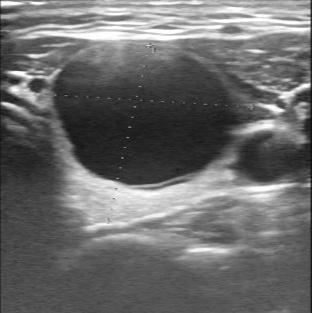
Grey-scale thyroid ultrasound image.
Calipers have been placed.
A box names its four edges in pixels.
The nodule is at left=49, top=41, right=236, bottom=191. Biopsy result: benign.